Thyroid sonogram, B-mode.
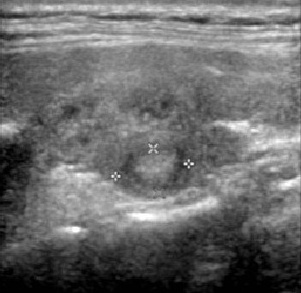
The image carries calipers.
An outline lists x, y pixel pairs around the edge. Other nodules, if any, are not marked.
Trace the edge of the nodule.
[183, 146, 155, 140, 139, 145, 130, 151, 122, 160, 112, 183, 131, 197, 140, 200, 158, 201, 177, 195, 192, 183, 194, 171, 193, 158]
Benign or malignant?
Malignant.